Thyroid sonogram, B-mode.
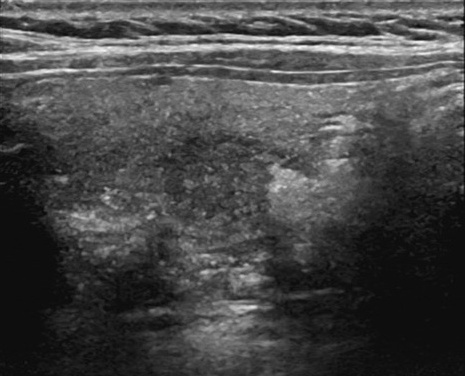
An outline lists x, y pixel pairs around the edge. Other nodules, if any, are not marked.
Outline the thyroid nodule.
[183, 139, 165, 157, 160, 170, 159, 184, 167, 221, 190, 239, 205, 242, 228, 242, 261, 228, 269, 207, 269, 170, 259, 148, 248, 141, 218, 133]
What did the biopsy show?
Biopsy result: malignant.